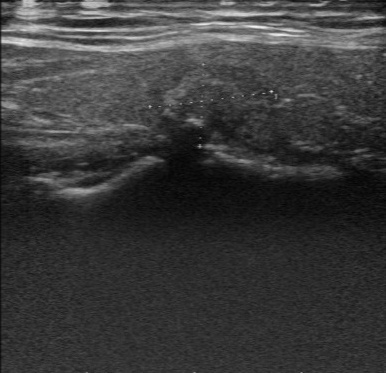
B-mode ultrasound of the thyroid.
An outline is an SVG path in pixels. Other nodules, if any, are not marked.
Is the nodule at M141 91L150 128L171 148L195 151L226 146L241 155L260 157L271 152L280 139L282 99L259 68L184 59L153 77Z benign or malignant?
Malignant.